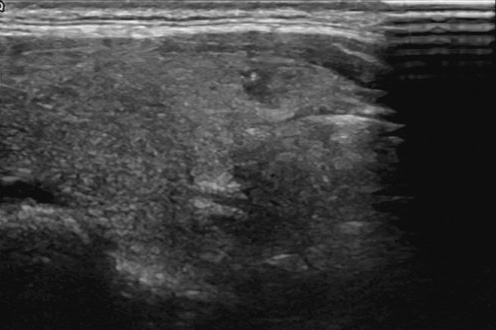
B-mode thyroid ultrasound.
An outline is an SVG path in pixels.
Findings: There is a thyroid nodule at M240 60L235 67L237 88L230 94L240 100L247 101L255 109L279 111L283 107V102L291 99V91L288 86L275 87L273 85L279 64L247 58Z.
Cytology: malignant.